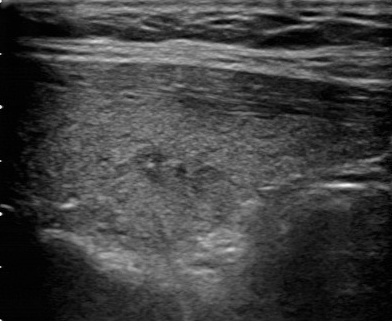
B-mode thyroid ultrasound.
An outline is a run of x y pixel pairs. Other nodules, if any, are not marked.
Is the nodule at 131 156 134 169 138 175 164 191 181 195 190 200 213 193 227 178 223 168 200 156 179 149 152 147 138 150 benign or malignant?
Benign.